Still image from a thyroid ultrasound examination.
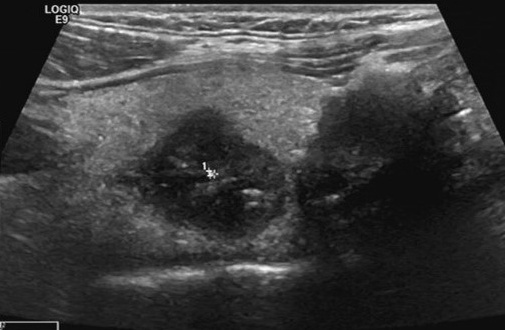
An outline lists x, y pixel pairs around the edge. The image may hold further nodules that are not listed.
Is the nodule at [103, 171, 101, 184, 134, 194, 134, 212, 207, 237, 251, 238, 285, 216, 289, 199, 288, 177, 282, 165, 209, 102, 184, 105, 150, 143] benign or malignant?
Malignant on needle biopsy.